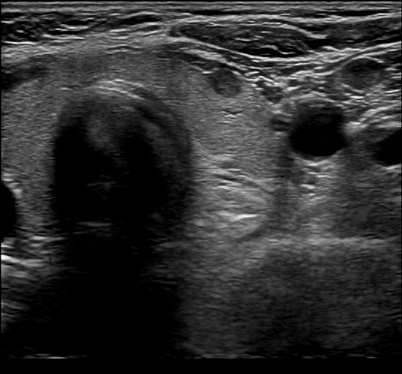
B-mode ultrasound of the thyroid.
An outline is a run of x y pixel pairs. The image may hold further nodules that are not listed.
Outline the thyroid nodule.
205 77 205 81 210 90 219 95 232 96 239 94 243 90 242 79 239 75 232 72 214 70 210 71
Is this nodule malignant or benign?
Benign.